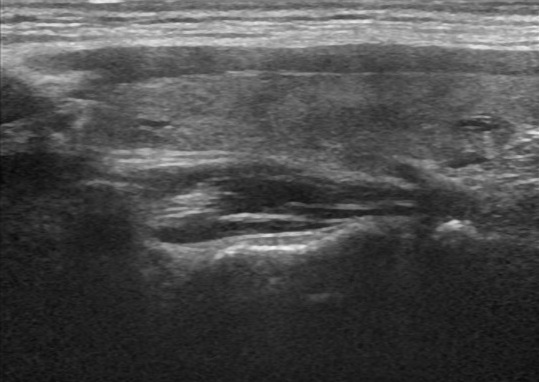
Still image from a thyroid ultrasound examination.
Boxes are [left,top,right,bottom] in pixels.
Thyroid nodule: [450,112,513,147]. It is recorded as benign.